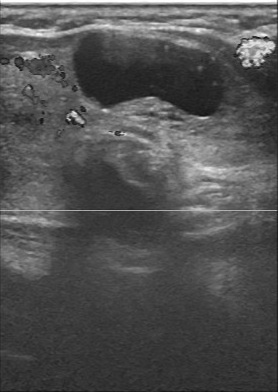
Still image from a thyroid ultrasound examination.
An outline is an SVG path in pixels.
Findings: A nodule is marked at M72 51L69 65L78 95L94 107L114 109L126 100L153 96L170 102L184 113L214 117L223 105L225 71L213 52L150 35L125 36L101 28L92 30Z.
Cytology: malignant.